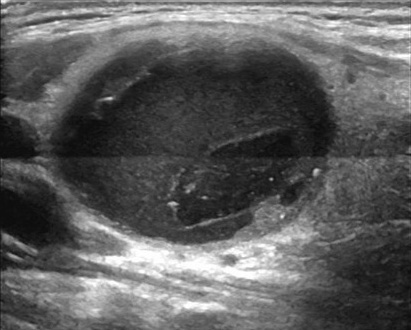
B-mode thyroid ultrasound.
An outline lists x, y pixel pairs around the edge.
A focal thyroid nodule is seen at [319, 66, 260, 38, 121, 43, 74, 82, 49, 141, 67, 184, 139, 235, 182, 245, 265, 238, 291, 223, 323, 184, 336, 114]. Benign on needle biopsy.